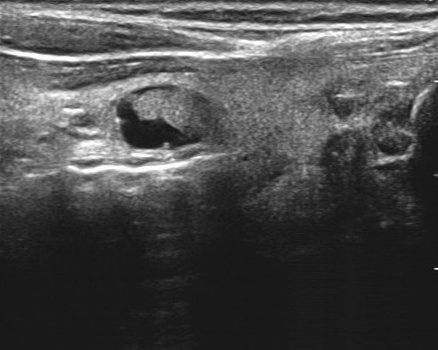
Thyroid sonogram, B-mode.
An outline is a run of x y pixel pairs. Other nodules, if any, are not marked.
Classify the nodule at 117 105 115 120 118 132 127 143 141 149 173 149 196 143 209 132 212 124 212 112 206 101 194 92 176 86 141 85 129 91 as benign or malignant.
Biopsy result: benign.